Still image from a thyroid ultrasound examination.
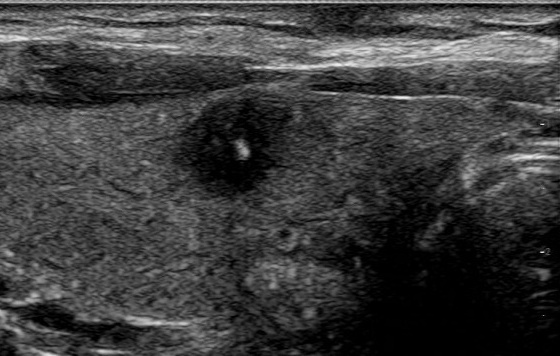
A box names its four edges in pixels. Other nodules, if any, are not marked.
The nodule is at left=181, top=100, right=283, bottom=197. It spans about a sixth of the image width. Needle biopsy: benign.